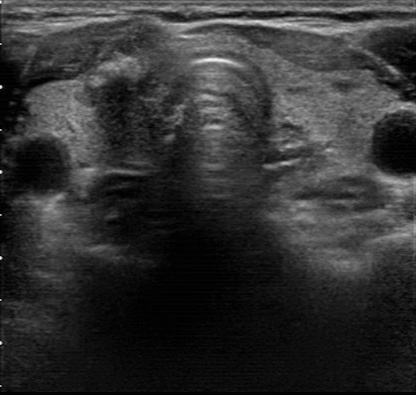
Still image from a thyroid ultrasound examination.
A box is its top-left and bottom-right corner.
Findings: A focal thyroid nodule is seen at (80, 55), (185, 167).
Cytology: malignant.